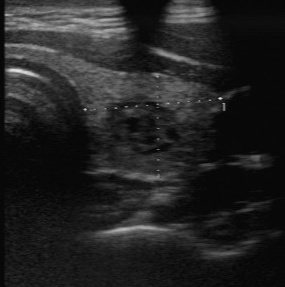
B-mode thyroid ultrasound.
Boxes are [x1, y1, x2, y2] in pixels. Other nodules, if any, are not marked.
Findings: There is a thyroid nodule at [107, 94, 178, 153].
Cytology: benign.